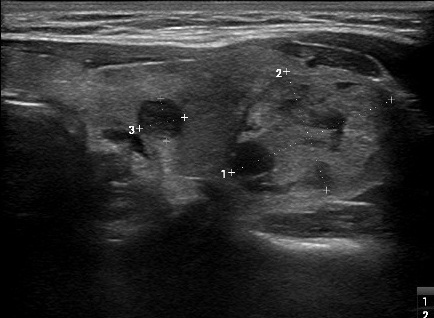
Thyroid sonogram, B-mode.
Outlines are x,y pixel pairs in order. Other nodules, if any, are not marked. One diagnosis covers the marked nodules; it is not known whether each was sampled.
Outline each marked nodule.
Two nodules are marked, from left to right: [134,108,134,123,138,134,150,140,166,143,178,138,184,128,186,118,182,110,176,103,167,99,153,99,144,101]; [395,101,369,75,317,66,284,71,254,92,228,140,231,176,239,187,265,195,328,198,364,188,382,177,397,149].
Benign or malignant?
The diagnosis recorded for this image is benign.